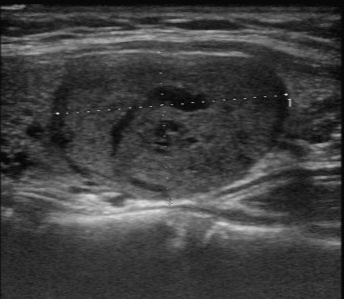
Still image from a thyroid ultrasound examination.
The image carries calipers.
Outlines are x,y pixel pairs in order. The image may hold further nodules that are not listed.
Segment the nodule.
[58,75,57,132,65,154,82,172,155,192,203,191,240,179,269,158,277,142,281,84,271,69,240,51,82,51,67,58]
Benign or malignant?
It was benign on biopsy.